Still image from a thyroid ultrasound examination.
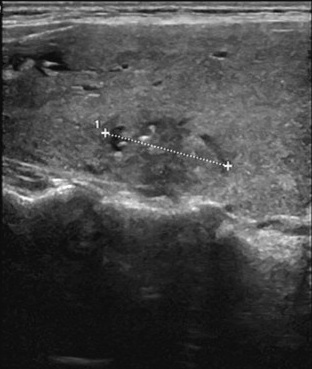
Calipers have been placed.
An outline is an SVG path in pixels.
Location: M101 133L98 146L106 173L118 186L134 195L170 201L192 199L223 186L231 173L232 156L225 145L206 128L190 121L149 116L116 124Z
Cytology: malignant